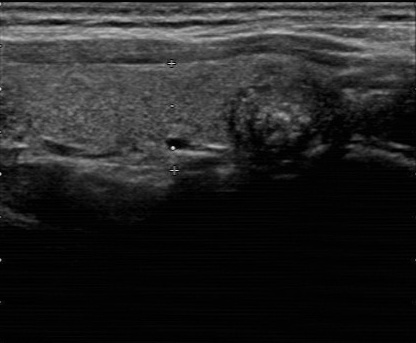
Grey-scale thyroid ultrasound image.
Calipers are visible.
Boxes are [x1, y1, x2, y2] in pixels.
There is a thyroid nodule at [220, 58, 351, 180]. Its width is about a third of the image's. Malignant on needle biopsy.